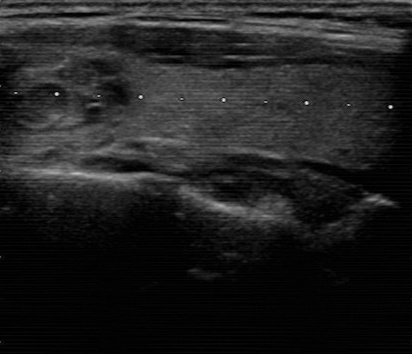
B-mode thyroid ultrasound.
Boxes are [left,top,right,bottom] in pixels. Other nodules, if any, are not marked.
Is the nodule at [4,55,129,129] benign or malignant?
Benign.